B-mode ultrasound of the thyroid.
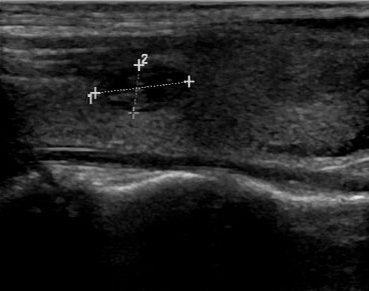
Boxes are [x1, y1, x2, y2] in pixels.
Benign nodule (needle biopsy): [96, 58, 191, 115]. Its width is about a quarter of the image's.